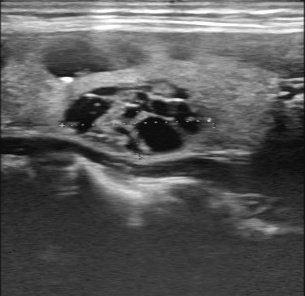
Thyroid sonogram, B-mode.
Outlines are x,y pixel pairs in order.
Biopsy-proven malignant nodule at [59,117,66,132,85,142,135,158,157,158,182,153,212,136,219,128,225,110,212,93,168,78,110,79,83,88,63,106].